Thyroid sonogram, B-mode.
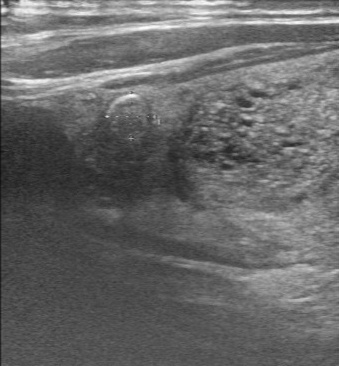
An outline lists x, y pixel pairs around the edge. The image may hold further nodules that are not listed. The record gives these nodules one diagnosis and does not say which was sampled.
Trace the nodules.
A lobed area that may be several touching nodules is marked at [339, 64, 328, 54, 183, 86, 164, 118, 148, 92, 116, 90, 102, 110, 100, 140, 114, 161, 144, 162, 161, 137, 169, 191, 188, 208, 287, 222, 315, 219, 339, 195].
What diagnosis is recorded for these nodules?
One diagnosis is recorded for this image: benign.